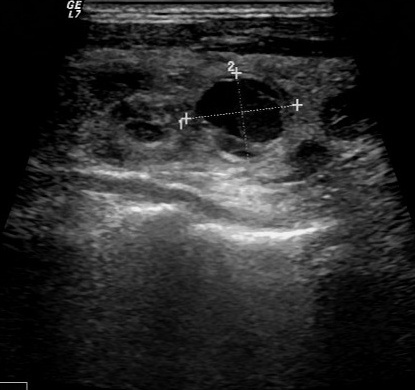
Still image from a thyroid ultrasound examination.
Calipers are visible.
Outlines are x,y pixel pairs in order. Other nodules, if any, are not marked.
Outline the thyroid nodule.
[230,72,216,78,197,94,190,125,195,132,211,141,227,155,252,163,263,161,277,153,291,136,301,113,302,103,300,99,263,74]
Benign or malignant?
Biopsy result: benign.